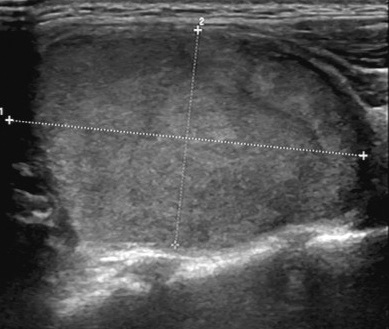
B-mode ultrasound of the thyroid.
The image carries calipers.
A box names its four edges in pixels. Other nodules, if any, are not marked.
Biopsy-proven benign nodule at left=29, top=25, right=377, bottom=256.